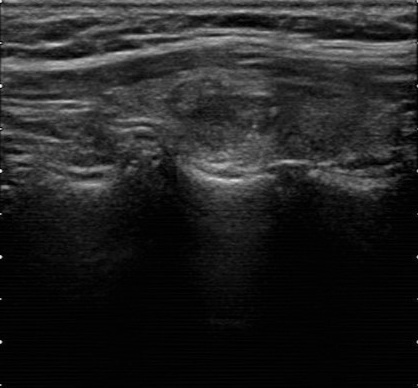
Neck ultrasound showing the thyroid, grey scale.
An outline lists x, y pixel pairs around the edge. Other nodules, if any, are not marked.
Location: [158, 93, 158, 104, 177, 121, 187, 123, 221, 123, 229, 116, 230, 90, 225, 83, 215, 78, 196, 73, 181, 76]
Cytology: malignant